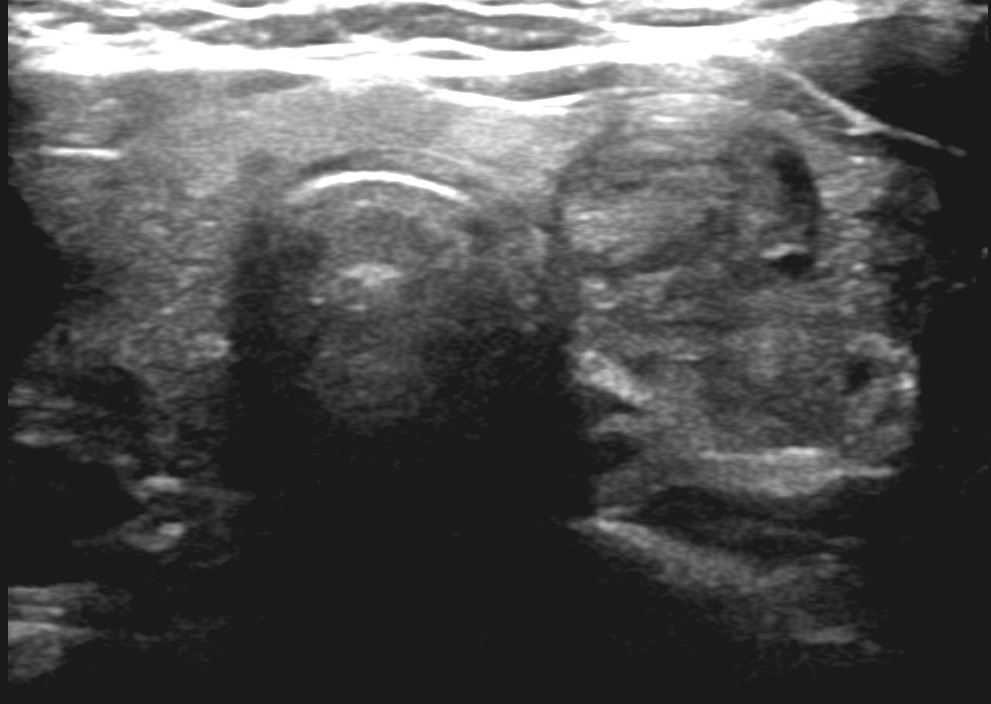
Thyroid sonogram, B-mode.
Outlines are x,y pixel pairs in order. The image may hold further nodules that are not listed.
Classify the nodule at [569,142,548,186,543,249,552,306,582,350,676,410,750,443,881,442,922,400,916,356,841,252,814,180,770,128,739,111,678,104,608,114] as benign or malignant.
Malignant.